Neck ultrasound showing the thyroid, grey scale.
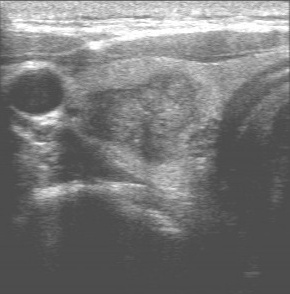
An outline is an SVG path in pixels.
nodule: M86 95L80 103V123L88 134L114 143L145 170L163 171L179 163L188 148V136L203 116V103L196 86L179 73L161 72L141 84L103 89Z
biopsy: malignant